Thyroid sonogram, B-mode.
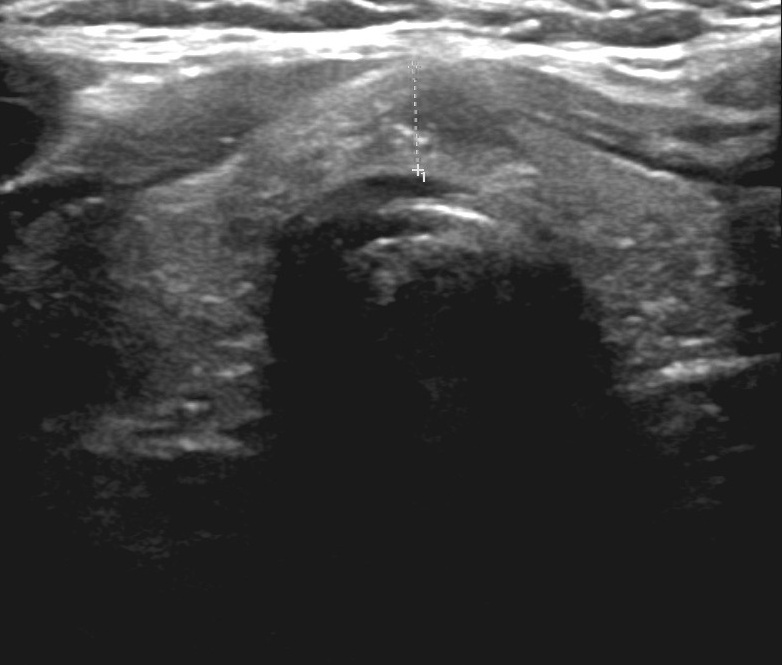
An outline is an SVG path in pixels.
Location: M370 103L367 121L370 136L383 151L408 162L471 177L489 174L524 157L527 138L505 99L482 86L460 80H427L387 90Z
Cytology: malignant